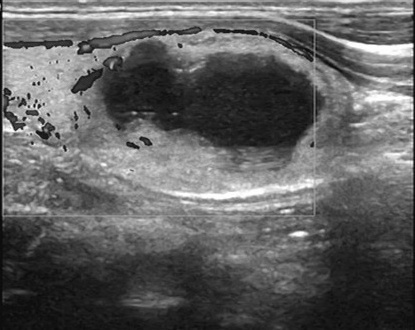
Ultrasound image of the thyroid gland.
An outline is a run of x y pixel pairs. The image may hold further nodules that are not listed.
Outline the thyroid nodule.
79 66 72 88 73 134 85 157 134 181 226 200 289 196 330 173 343 150 347 83 312 53 269 32 141 31 96 48
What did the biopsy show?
Benign.